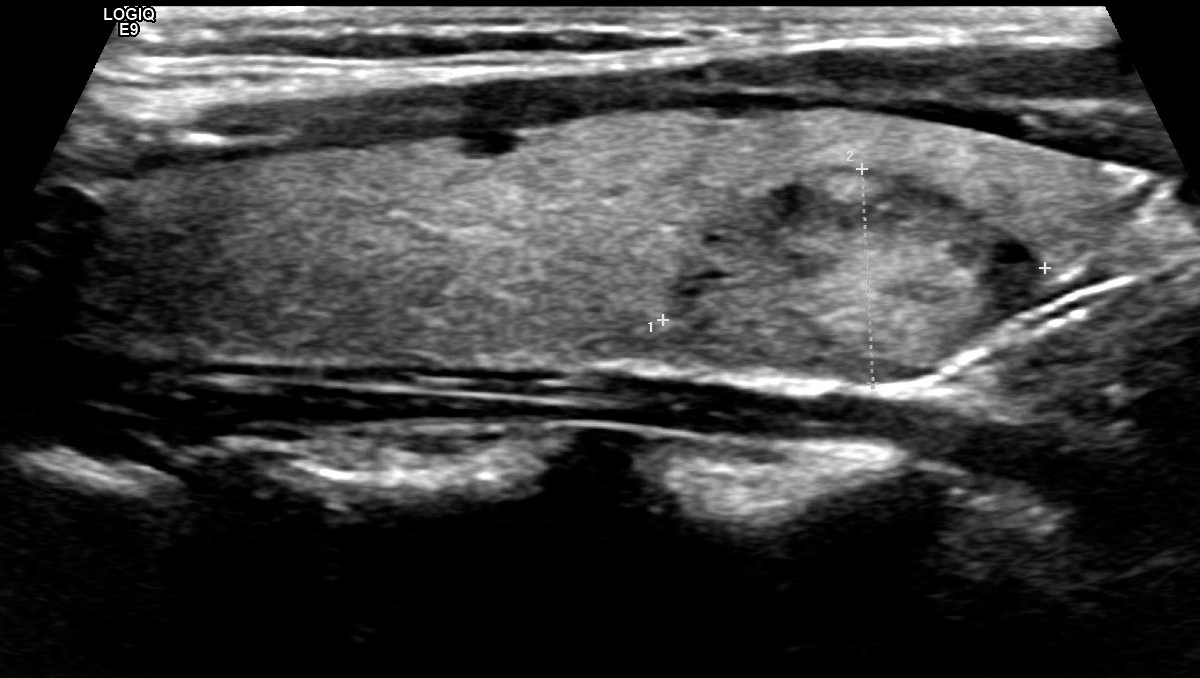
Still image from a thyroid ultrasound examination.
Calipers have been placed.
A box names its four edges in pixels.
There is a thyroid nodule at left=652, top=162, right=1046, bottom=385. Biopsy result: benign.